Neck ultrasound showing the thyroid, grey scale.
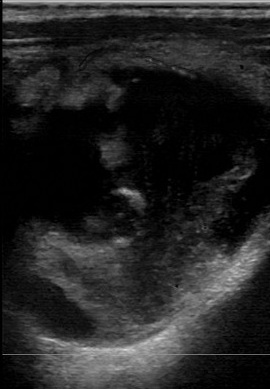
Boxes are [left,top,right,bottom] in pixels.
Benign nodule (needle biopsy): [3,45,270,339].